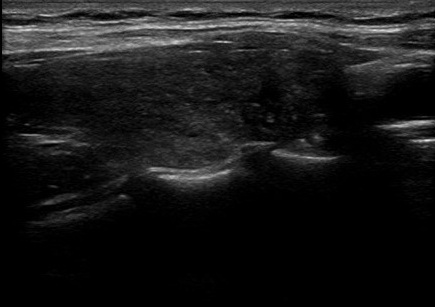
Grey-scale thyroid ultrasound image.
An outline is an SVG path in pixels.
Findings: There is a thyroid nodule at M277 48L269 52L263 64L262 75L238 96L234 106L236 114L246 132L258 141L306 153L320 151L333 140L336 130L329 107L335 93L332 71L313 50Z.
Cytology: malignant.